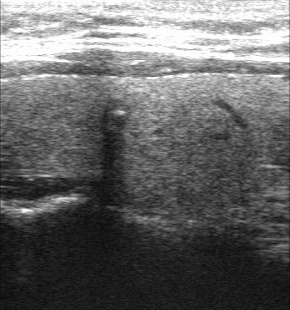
Grey-scale thyroid ultrasound image.
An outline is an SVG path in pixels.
Finding: There is a thyroid nodule at M114 95L107 98L102 111L101 121L104 129L110 132L119 133L127 128L132 122L134 112V102L127 98Z.
Biopsy outcome: malignant.